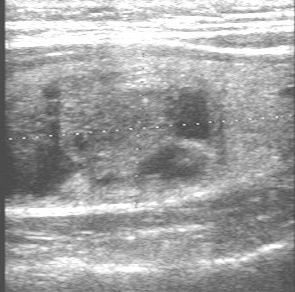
Grey-scale thyroid ultrasound image.
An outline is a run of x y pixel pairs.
Ultrasound: There is a thyroid nodule at 52 81 50 117 59 161 72 173 127 177 161 166 177 137 181 116 179 98 173 86 141 79 56 78.
Biopsy: benign.